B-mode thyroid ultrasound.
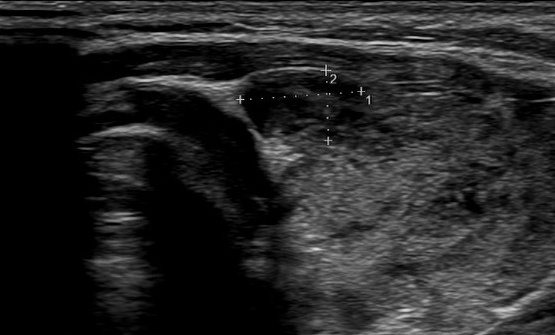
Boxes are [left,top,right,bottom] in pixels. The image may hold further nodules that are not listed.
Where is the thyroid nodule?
[238,69,363,145]
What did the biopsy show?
Needle biopsy: benign.